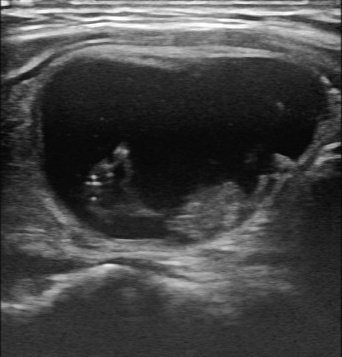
Thyroid sonogram, B-mode.
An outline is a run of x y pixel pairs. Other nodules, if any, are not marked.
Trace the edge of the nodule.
31 111 36 163 58 206 107 241 185 248 231 234 272 198 305 155 327 104 313 71 279 58 80 53 46 75
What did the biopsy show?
Biopsy result: benign.